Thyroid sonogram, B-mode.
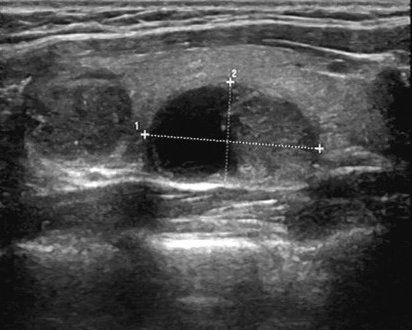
Calipers have been placed.
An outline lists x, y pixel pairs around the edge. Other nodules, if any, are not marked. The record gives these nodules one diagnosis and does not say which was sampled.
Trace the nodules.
Two nodules are marked, from left to right: [96, 61, 89, 65, 46, 70, 41, 76, 31, 76, 23, 86, 20, 124, 23, 142, 42, 158, 61, 168, 83, 172, 108, 166, 120, 159, 128, 144, 134, 112, 130, 88, 123, 73]; [143, 125, 143, 178, 173, 184, 206, 183, 280, 191, 310, 187, 320, 172, 323, 122, 314, 111, 283, 92, 243, 82, 179, 87, 154, 106].
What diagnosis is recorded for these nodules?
One diagnosis is recorded for this image: benign.